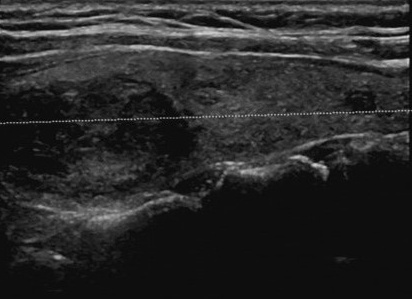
B-mode thyroid ultrasound.
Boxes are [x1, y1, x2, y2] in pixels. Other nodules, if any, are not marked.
A thyroid nodule, benign on biopsy, at [0, 71, 206, 206].